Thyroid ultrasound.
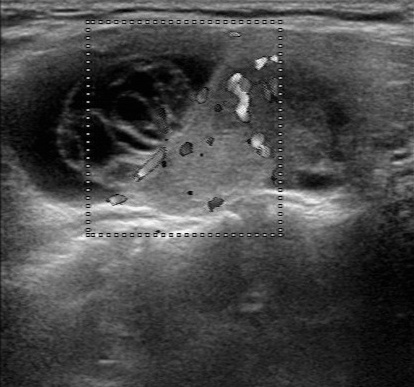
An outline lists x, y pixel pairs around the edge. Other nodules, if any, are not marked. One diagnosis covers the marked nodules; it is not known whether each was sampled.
{"nodules": [{"outline": [211, 65, 173, 44, 91, 33, 59, 44, 28, 61, 5, 106, 6, 145, 35, 187, 57, 207, 110, 201, 137, 184, 195, 116, 215, 78]}, {"outline": [239, 65, 226, 91, 226, 111, 274, 183, 288, 191, 331, 194, 350, 190, 361, 181, 367, 169, 370, 143, 366, 111, 350, 79, 333, 67, 284, 54, 264, 55]}], "recorded_diagnosis": "benign"}